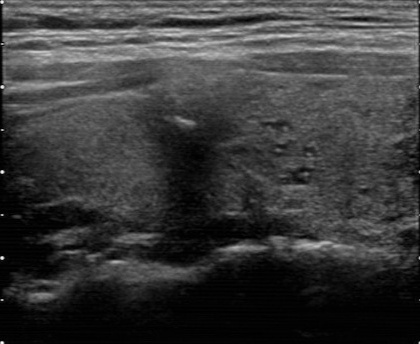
B-mode ultrasound of the thyroid.
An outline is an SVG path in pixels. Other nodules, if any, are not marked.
Ultrasound: There is a thyroid nodule at M153 134L167 148L188 154H207L227 149L245 137L239 120L228 108L208 101L172 102L165 109Z.
Biopsy: malignant.